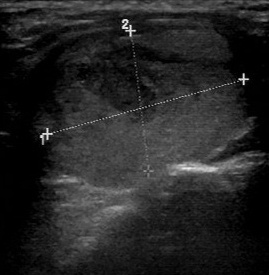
Still image from a thyroid ultrasound examination.
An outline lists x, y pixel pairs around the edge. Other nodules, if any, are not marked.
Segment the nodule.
[231, 45, 213, 29, 169, 26, 96, 36, 61, 48, 41, 82, 38, 132, 44, 147, 66, 170, 109, 181, 140, 180, 194, 157, 230, 132, 243, 113, 246, 82]
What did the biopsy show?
Benign.